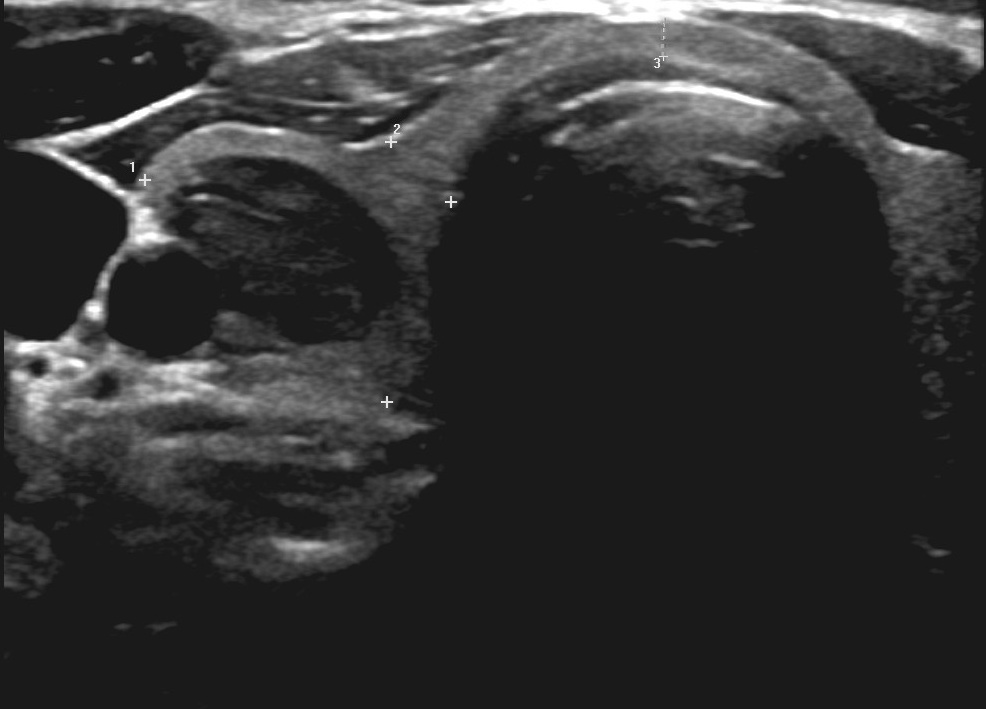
B-mode thyroid ultrasound.
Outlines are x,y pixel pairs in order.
A nodule is marked at [160,187,155,224,190,277,245,328,298,346,350,349,370,341,389,324,404,294,406,247,383,209,334,170,271,149,239,149,193,160]. It spans about a quarter of the image width. Needle biopsy: benign.